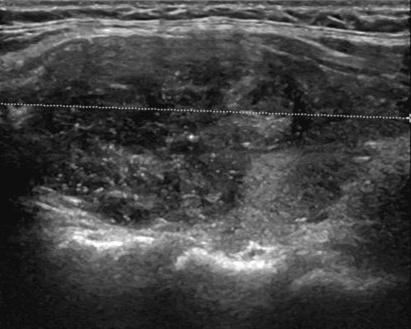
Grey-scale thyroid ultrasound image.
The image carries calipers.
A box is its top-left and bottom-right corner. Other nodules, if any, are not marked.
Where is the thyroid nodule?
(0, 28), (409, 263)
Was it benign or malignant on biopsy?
Needle biopsy: benign.